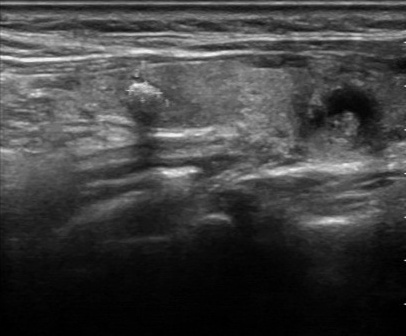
Still image from a thyroid ultrasound examination.
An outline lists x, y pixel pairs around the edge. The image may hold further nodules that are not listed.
Thyroid nodule: [131, 84, 125, 91, 125, 104, 129, 114, 139, 127, 158, 128, 163, 114, 165, 92, 156, 85, 145, 80]. Biopsy result: benign.